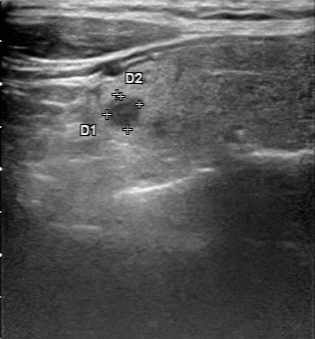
Grey-scale thyroid ultrasound image.
The image carries calipers.
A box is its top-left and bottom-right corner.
A thyroid nodule, malignant on biopsy, at (102, 91), (141, 133).